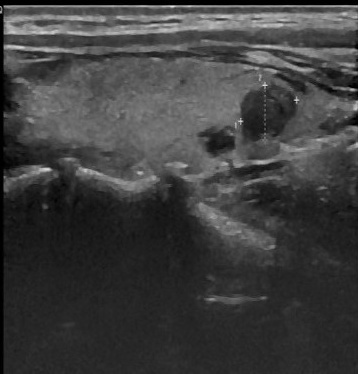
B-mode ultrasound of the thyroid.
The image carries calipers.
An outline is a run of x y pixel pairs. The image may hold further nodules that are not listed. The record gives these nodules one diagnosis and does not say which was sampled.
There are two marked nodules (left to right): 196 129 197 138 210 158 221 156 237 150 237 132 233 124 210 122; 296 95 271 79 264 80 248 88 239 101 243 142 250 144 257 141 274 141 278 138 290 122 296 119 298 111 298 99. The diagnosis recorded for this image is benign.